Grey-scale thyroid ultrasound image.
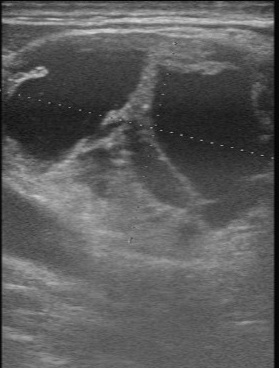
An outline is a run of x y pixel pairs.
Nodule: 20 54 2 115 8 166 19 191 53 222 133 257 170 260 228 254 252 236 267 210 272 77 261 39 219 29 80 26 49 33
Biopsy result: benign